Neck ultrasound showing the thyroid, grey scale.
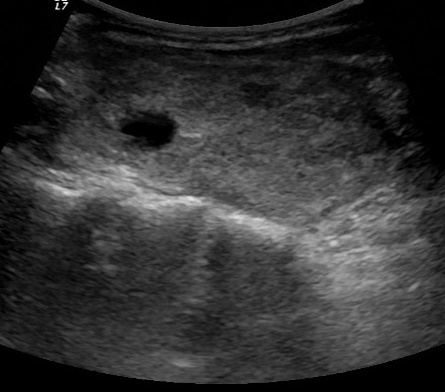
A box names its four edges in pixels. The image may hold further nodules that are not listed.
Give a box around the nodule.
left=120, top=109, right=179, bottom=152
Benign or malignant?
Cytology from needle biopsy was benign.